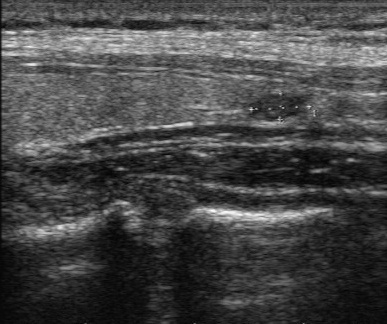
Thyroid sonogram, B-mode.
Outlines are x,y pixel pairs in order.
Findings: A nodule is marked at [247,103,247,110,250,115,254,118,263,121,281,122,284,120,289,120,310,108,309,98,290,94,267,95,252,99]. Its width is about a sixth of the image's.
Cytology: benign.